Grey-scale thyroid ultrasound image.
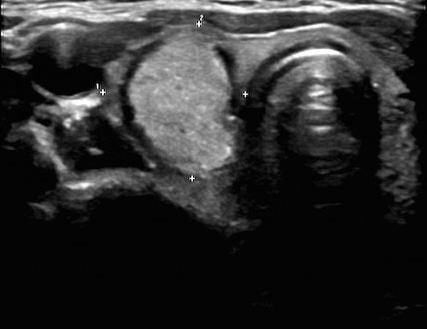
The image carries calipers.
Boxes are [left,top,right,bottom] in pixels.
The nodule is at [124,30,244,179]. Malignant on needle biopsy.